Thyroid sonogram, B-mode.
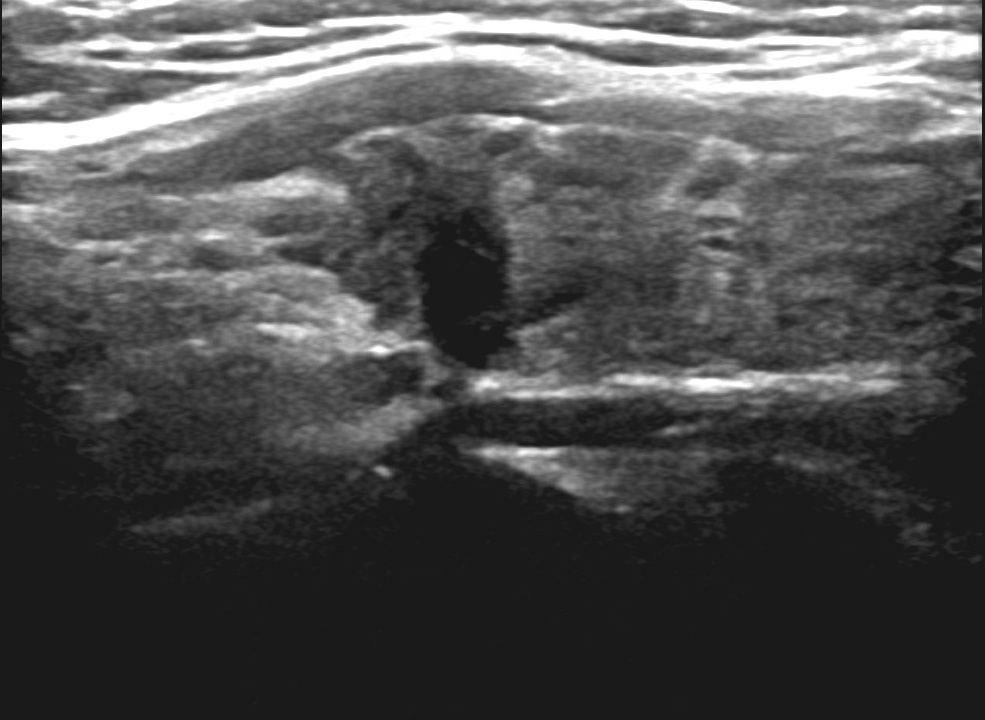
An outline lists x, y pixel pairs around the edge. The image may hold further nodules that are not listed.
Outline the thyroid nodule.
[468, 205, 442, 210, 428, 229, 416, 260, 416, 301, 422, 333, 438, 362, 473, 375, 503, 356, 520, 321, 511, 242, 496, 216]
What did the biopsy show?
Malignant.